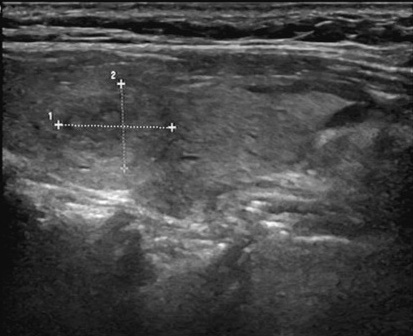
B-mode ultrasound of the thyroid.
Calipers have been placed.
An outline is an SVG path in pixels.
A nodule is marked at M62 99L57 107L59 141L80 160L94 167L123 171L142 168L160 159L172 143L175 121L167 101L155 90L138 81H95Z. Needle biopsy: benign.